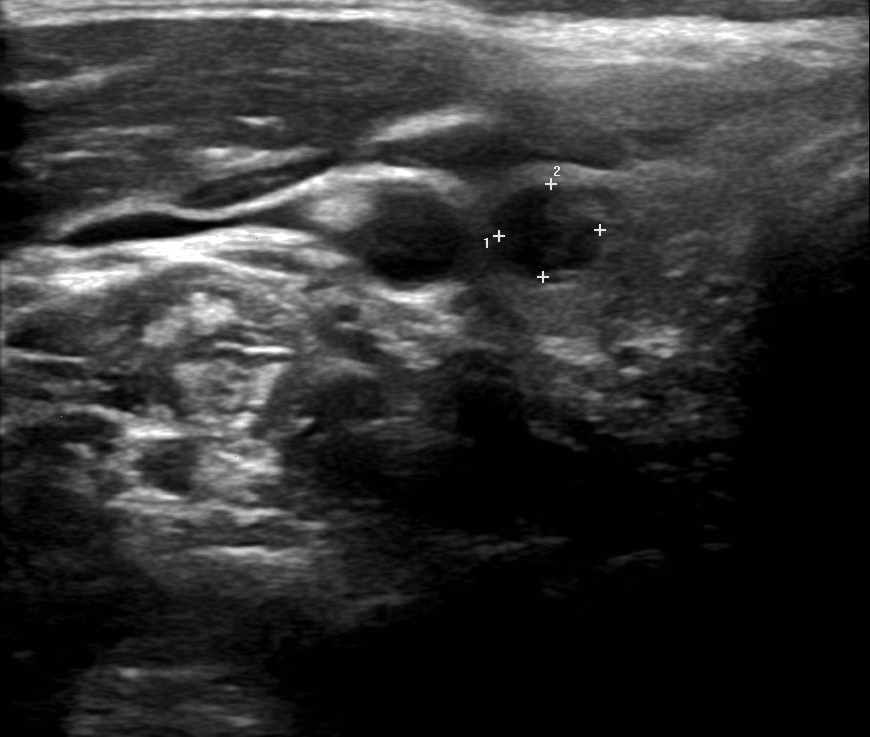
Thyroid sonogram, B-mode.
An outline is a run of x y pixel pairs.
Nodule: 494 200 485 221 486 249 496 265 513 280 539 289 554 284 577 286 598 266 607 233 628 231 633 217 616 189 577 182 524 183
Biopsy result: malignant